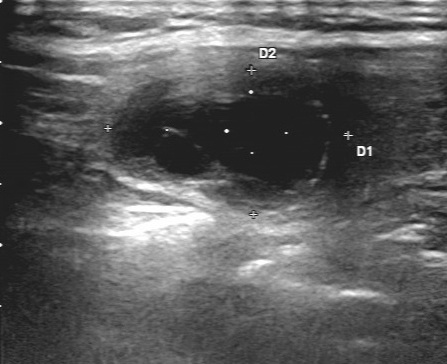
Grey-scale thyroid ultrasound image.
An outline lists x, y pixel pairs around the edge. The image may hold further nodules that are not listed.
{"nodules": [{"outline": [333, 121, 320, 96, 287, 75, 168, 75, 131, 94, 110, 133, 113, 157, 140, 177, 177, 180, 220, 199, 254, 201, 286, 195, 315, 181, 327, 166]}], "biopsy": "benign"}